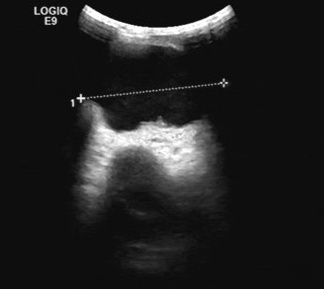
B-mode thyroid ultrasound.
Calipers are visible.
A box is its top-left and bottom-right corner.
nodule: (82, 44), (228, 132)
biopsy: benign